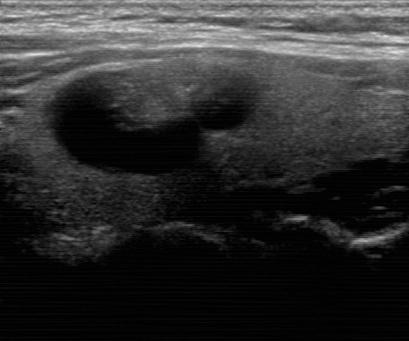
Grey-scale thyroid ultrasound image.
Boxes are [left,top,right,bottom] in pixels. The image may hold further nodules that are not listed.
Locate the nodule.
[46,56,257,175]
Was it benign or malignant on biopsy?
Benign.